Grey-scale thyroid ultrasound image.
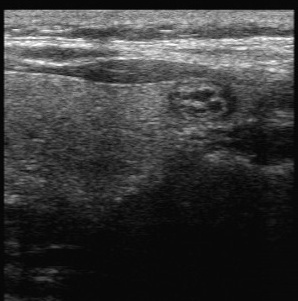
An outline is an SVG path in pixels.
nodule: M171 91V114L176 118L188 123H211L219 121L229 115L233 105L231 95L223 84L215 80L185 81L178 84Z
biopsy: benign